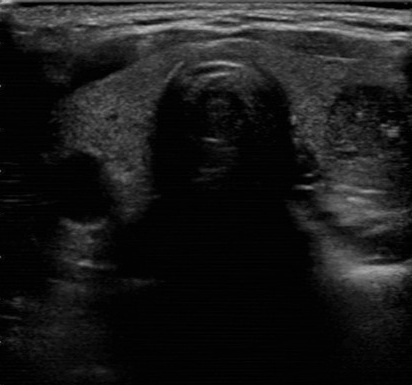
B-mode thyroid ultrasound.
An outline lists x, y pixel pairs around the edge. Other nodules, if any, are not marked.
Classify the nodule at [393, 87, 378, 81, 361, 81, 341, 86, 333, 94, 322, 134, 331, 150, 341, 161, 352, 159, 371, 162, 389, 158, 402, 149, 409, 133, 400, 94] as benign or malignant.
Needle biopsy: malignant.